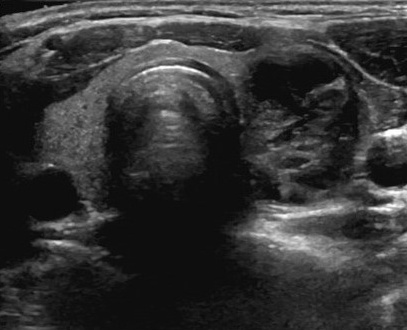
Grey-scale thyroid ultrasound image.
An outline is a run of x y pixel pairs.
Benign nodule (needle biopsy): 241 58 232 86 246 157 271 172 285 196 294 202 319 204 346 193 359 146 359 101 355 80 344 64 320 52 265 52.